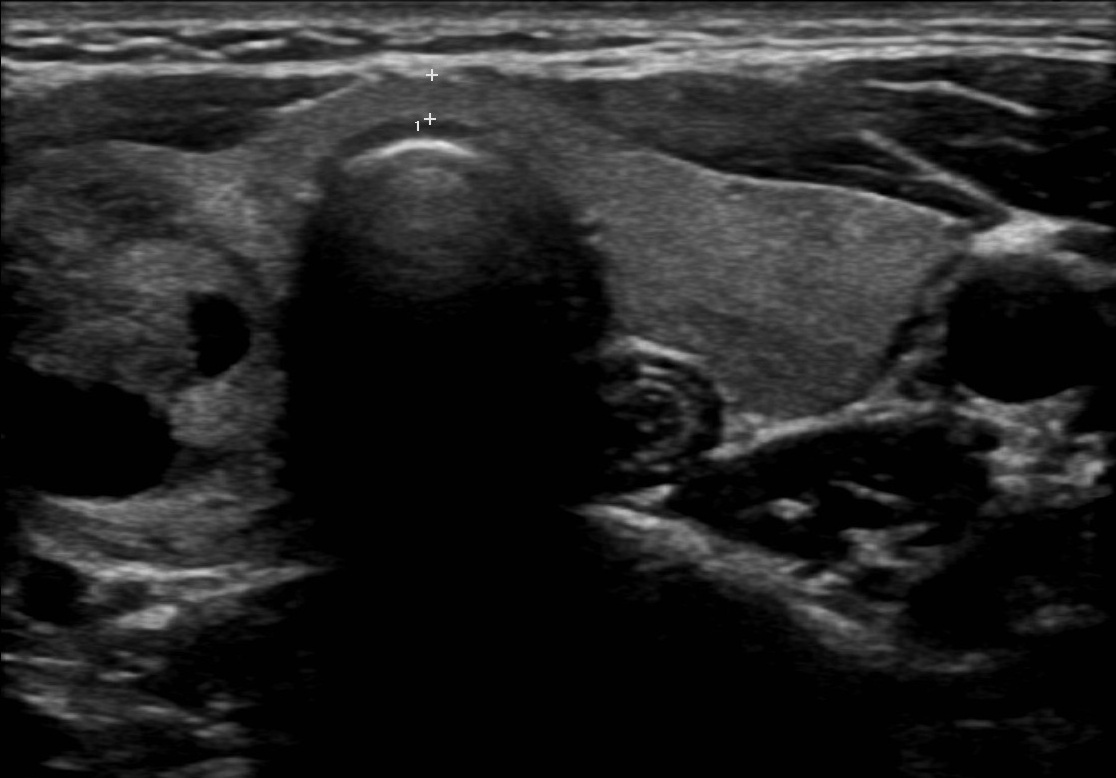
Grey-scale thyroid ultrasound image.
Calipers are visible.
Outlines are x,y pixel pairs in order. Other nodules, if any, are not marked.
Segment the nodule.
[103,248,47,288,21,333,3,416,10,472,36,506,99,533,202,544,262,528,292,490,294,392,281,322,260,269,179,237]
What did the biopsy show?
Benign.